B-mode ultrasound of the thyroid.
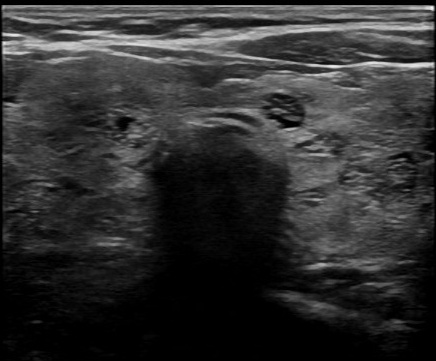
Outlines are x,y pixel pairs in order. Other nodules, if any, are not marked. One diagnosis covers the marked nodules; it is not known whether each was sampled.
Ultrasound: There are three marked nodules (left to right): [144,87,89,93,60,90,48,102,43,126,31,140,51,155,45,172,16,180,4,197,1,248,7,256,122,260,150,250,155,218,152,175,172,147,165,119]; [263,90,259,95,257,105,261,114,275,127,280,130,292,132,299,130,309,121,307,106,314,102,316,93,289,85,281,85]; [413,107,400,95,380,96,327,114,292,137,288,146,294,160,294,206,298,213,342,197,376,224,398,233,431,212,436,189,436,153].
Diagnosis: benign, recorded for the image as a whole.